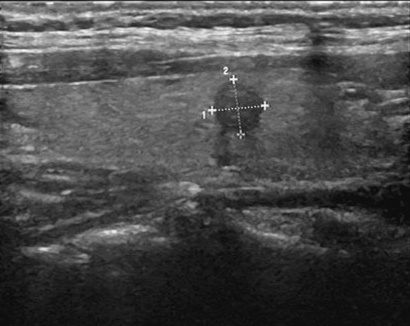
Grey-scale thyroid ultrasound image.
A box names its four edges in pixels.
Malignant nodule (needle biopsy): left=213, top=78, right=266, bottom=136.